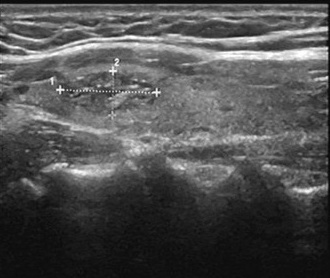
Neck ultrasound showing the thyroid, grey scale.
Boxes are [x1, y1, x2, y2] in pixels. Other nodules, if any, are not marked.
{"nodules": [{"box": [60, 72, 154, 115]}], "biopsy": "benign"}